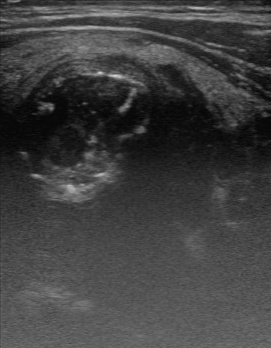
Neck ultrasound showing the thyroid, grey scale.
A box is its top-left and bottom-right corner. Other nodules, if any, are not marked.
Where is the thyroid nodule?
(6, 51), (165, 203)
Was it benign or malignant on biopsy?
Malignant.